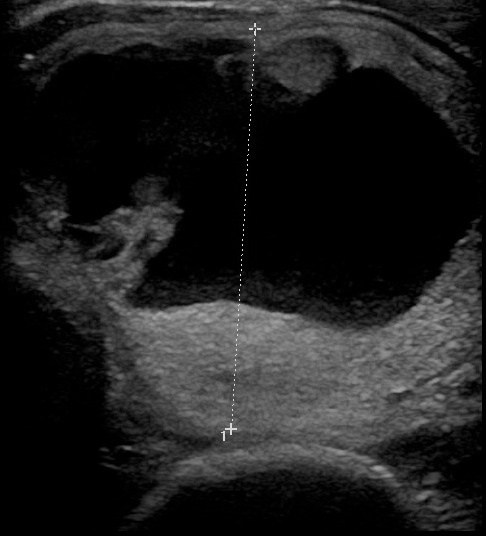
Neck ultrasound showing the thyroid, grey scale.
Calipers are visible.
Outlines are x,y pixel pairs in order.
Nodule: [481,128,459,81,372,23,120,36,52,55,6,101,0,216,8,240,79,296,319,335,378,331,449,292,471,259]
Biopsy result: benign